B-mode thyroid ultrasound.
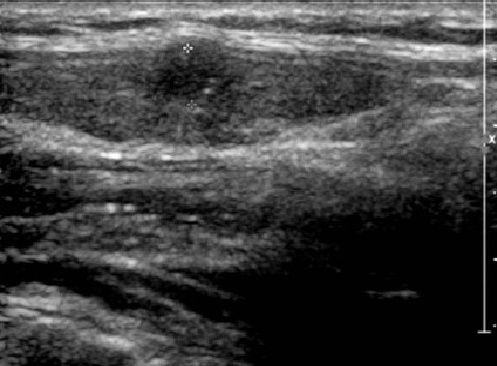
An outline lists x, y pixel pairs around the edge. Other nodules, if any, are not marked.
{"nodules": [{"outline": [153, 51, 143, 71, 138, 94, 140, 128, 154, 137, 202, 147, 227, 144, 238, 132, 252, 106, 251, 87, 239, 62, 223, 50, 208, 46, 173, 44]}], "biopsy": "malignant"}